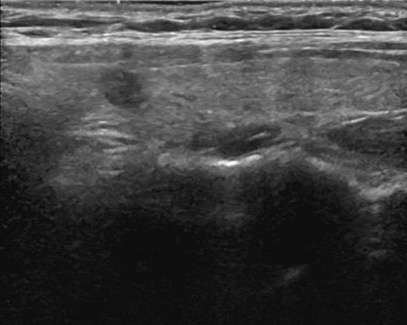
B-mode ultrasound of the thyroid.
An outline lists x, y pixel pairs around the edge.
There is a thyroid nodule at [100, 64, 97, 79, 97, 87, 102, 98, 111, 107, 128, 114, 133, 115, 141, 111, 143, 104, 148, 98, 144, 78, 131, 71]. Cytology from needle biopsy was benign.